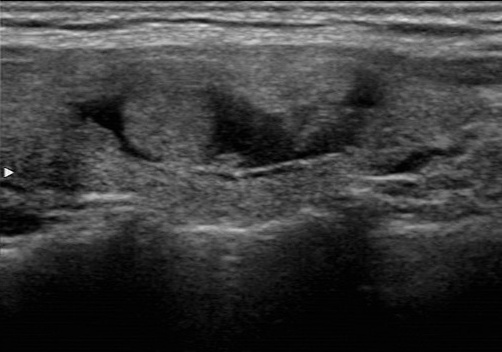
Neck ultrasound showing the thyroid, grey scale.
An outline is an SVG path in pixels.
A nodule is marked at M384 90L371 69L332 57L152 59L95 77L74 100L72 114L93 143L131 161L250 179L361 145L379 124Z. Its width is about three fifths of the image's. Benign on needle biopsy.